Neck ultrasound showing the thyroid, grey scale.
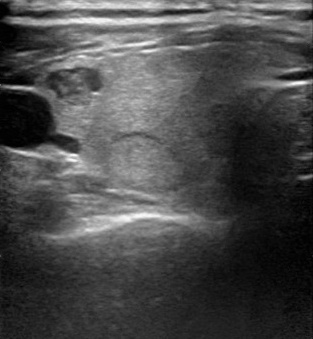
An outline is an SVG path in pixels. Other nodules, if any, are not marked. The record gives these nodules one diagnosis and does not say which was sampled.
Two nodules are marked, from left to right: M46 78L49 90L54 99L62 103L86 107L89 98L91 96L98 95L107 82L102 72L91 67L85 66L55 70Z; M119 139L115 150L113 170L117 179L134 189L146 192L180 189L185 175L183 164L158 138L143 131H131Z. One diagnosis is recorded for this image: benign.